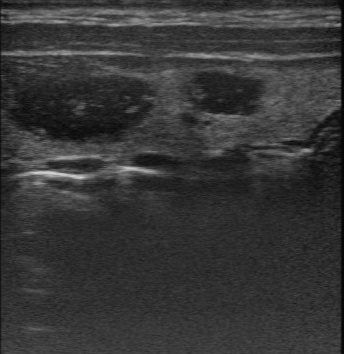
Still image from a thyroid ultrasound examination.
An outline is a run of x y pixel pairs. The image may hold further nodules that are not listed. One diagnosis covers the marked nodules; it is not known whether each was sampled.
Two nodules are marked, from left to right: 7 120 19 132 52 141 113 138 137 128 152 114 157 101 156 90 134 79 28 80 8 94; 192 86 192 100 203 111 217 115 251 114 254 113 258 102 257 88 250 80 237 77 206 76 198 79. One diagnosis is recorded for this image: benign.